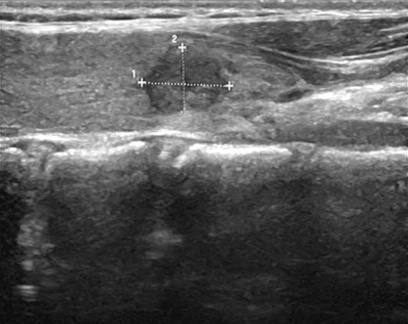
Neck ultrasound showing the thyroid, grey scale.
Calipers are visible.
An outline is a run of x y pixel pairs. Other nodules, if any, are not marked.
Thyroid nodule: 242 73 237 64 225 55 197 44 178 40 157 49 142 73 131 84 126 84 146 98 146 108 141 111 147 115 208 114 223 103. It was malignant on biopsy.